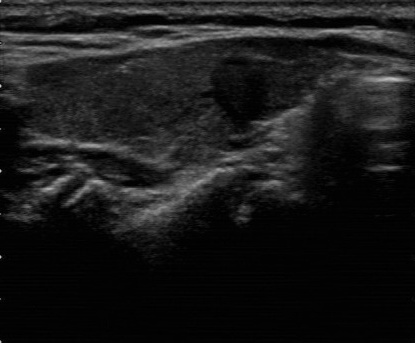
Still image from a thyroid ultrasound examination.
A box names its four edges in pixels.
A focal thyroid nodule is seen at left=207, top=49, right=266, bottom=136. Cytology from needle biopsy was malignant.